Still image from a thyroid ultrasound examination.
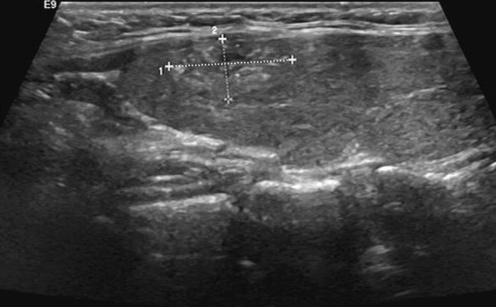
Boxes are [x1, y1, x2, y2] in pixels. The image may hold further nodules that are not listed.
{"nodules": [{"box": [169, 35, 294, 103]}], "biopsy": "malignant"}